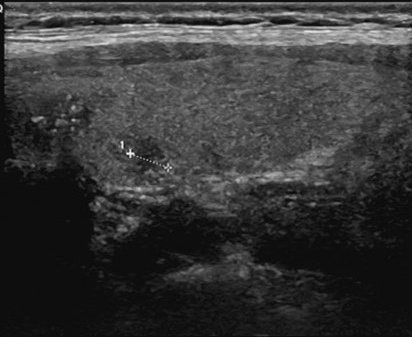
Neck ultrasound showing the thyroid, grey scale.
Calipers have been placed.
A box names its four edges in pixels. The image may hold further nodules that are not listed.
Finding: There is a thyroid nodule at left=29, top=88, right=91, bottom=139. It spans about a sixth of the image width.
Biopsy outcome: malignant.